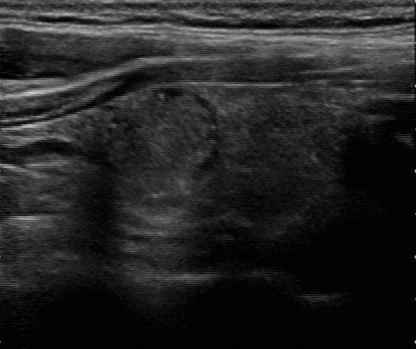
Thyroid sonogram, B-mode.
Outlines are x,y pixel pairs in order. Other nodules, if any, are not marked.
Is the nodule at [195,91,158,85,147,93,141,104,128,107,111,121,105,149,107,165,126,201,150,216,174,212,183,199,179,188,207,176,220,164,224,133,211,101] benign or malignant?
Malignant.